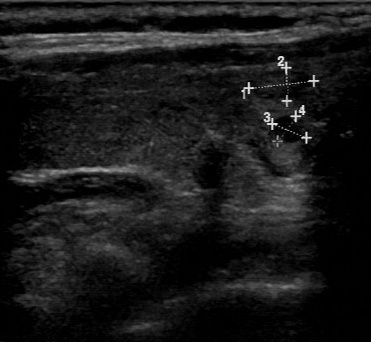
Grey-scale thyroid ultrasound image.
Calipers have been placed.
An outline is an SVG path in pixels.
A thyroid nodule, benign on biopsy, at M272 63L246 79L247 88L254 95L257 110L268 133L275 141L290 145L302 139L307 131L300 115L302 100L317 82L315 78L295 66L286 63Z.